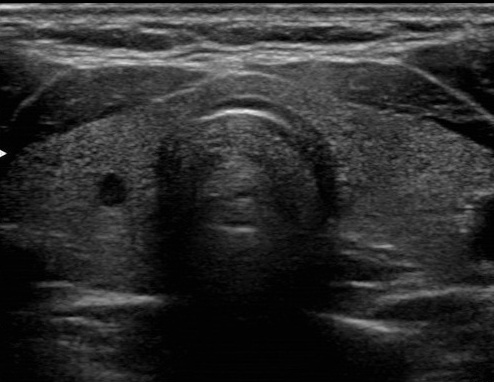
Neck ultrasound showing the thyroid, grey scale.
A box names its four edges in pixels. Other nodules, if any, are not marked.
Nodule: left=93, top=170, right=129, bottom=208
Recorded diagnosis: benign